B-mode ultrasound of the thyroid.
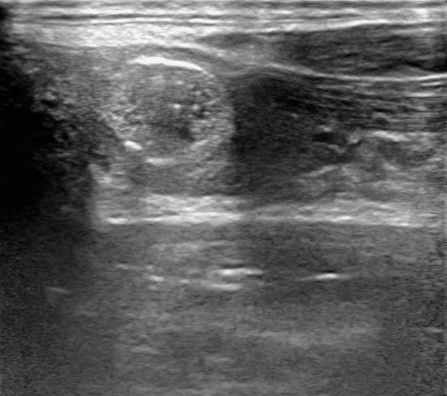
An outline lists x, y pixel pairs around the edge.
Location: [118, 64, 104, 89, 101, 100, 103, 114, 115, 139, 134, 150, 147, 163, 176, 168, 216, 153, 235, 127, 234, 94, 213, 71, 185, 60, 155, 55, 138, 56]
Cytology: benign